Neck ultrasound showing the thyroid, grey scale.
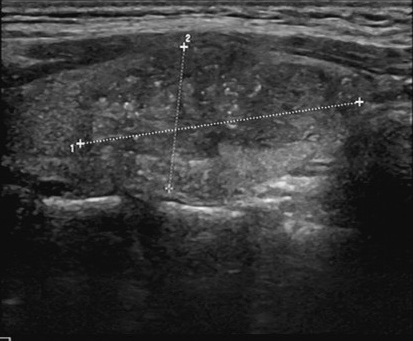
Calipers are visible.
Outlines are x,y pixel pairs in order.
Malignant nodule (needle biopsy): [47,169,69,182,73,199,222,210,284,177,330,182,352,119,374,103,412,102,410,76,275,61,236,41,154,48,140,64,108,68,81,84].